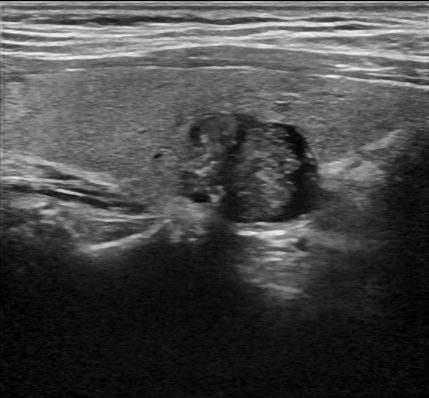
Thyroid sonogram, B-mode.
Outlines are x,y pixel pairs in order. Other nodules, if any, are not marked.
Finding: A nodule is marked at [188,124,183,140,189,157,179,167,173,194,189,199,218,218,241,225,289,224,328,210,343,198,324,183,321,161,304,126,265,121,238,112,208,114].
Biopsy outcome: malignant.